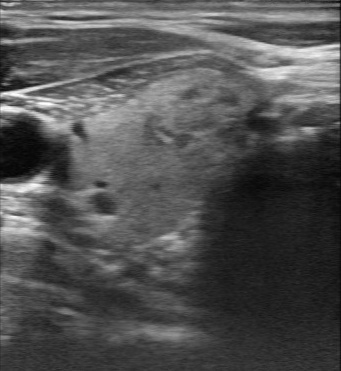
Thyroid sonogram, B-mode.
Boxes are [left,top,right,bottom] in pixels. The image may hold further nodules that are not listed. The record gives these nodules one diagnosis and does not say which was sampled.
Ultrasound: Two nodules are marked, from left to right: [87,192,118,218]; [138,84,241,151].
Diagnosis: malignant, recorded for the image as a whole.